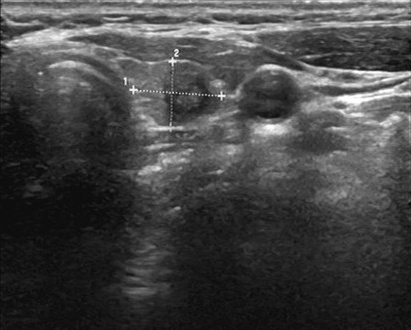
Still image from a thyroid ultrasound examination.
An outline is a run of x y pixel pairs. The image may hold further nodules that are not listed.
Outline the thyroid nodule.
220 77 197 60 174 59 153 63 145 76 130 89 142 115 148 117 159 132 186 131 207 126 215 116 224 113 228 106 228 88
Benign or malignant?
Malignant.